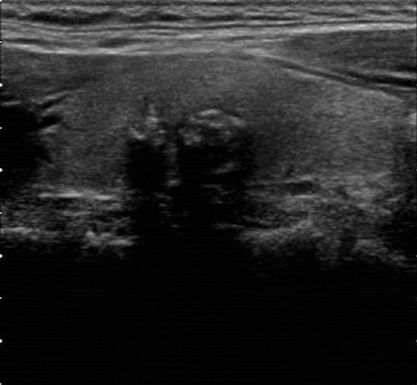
B-mode thyroid ultrasound.
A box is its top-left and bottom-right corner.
Malignant nodule (needle biopsy): (128, 99), (266, 196). It spans about a third of the image width.